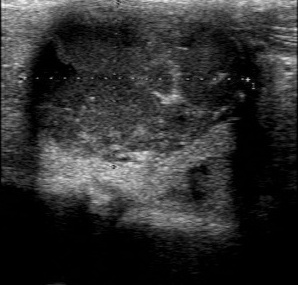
Thyroid sonogram, B-mode.
Calipers are visible.
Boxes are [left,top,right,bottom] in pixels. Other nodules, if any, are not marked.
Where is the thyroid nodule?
[23,8,252,167]
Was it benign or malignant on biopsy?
Benign on needle biopsy.